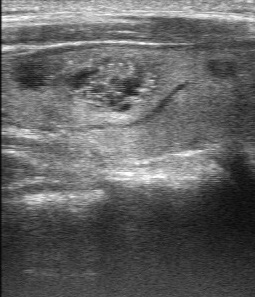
Neck ultrasound showing the thyroid, grey scale.
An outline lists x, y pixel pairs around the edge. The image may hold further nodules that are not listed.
{"nodules": [{"outline": [7, 67, 8, 79, 14, 85, 57, 104, 91, 113, 127, 113, 145, 104, 163, 88, 170, 67, 170, 55, 157, 46, 143, 43, 50, 43, 19, 53]}], "biopsy": "benign"}